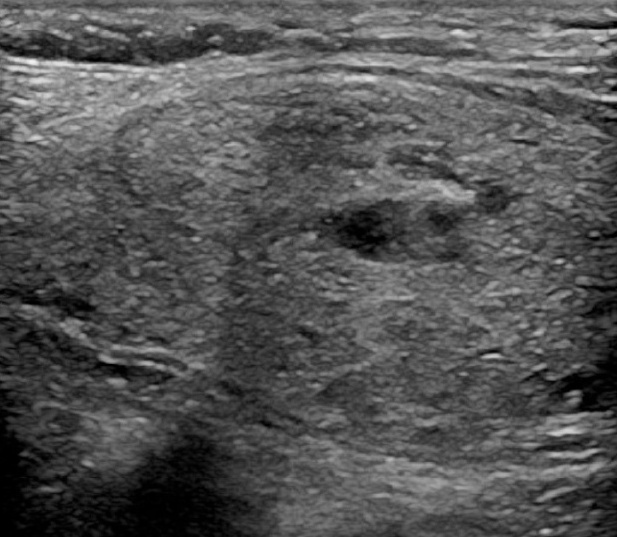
Thyroid sonogram, B-mode.
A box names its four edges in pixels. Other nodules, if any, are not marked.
A focal thyroid nodule is seen at left=122, top=105, right=545, bottom=291. Biopsy result: benign.